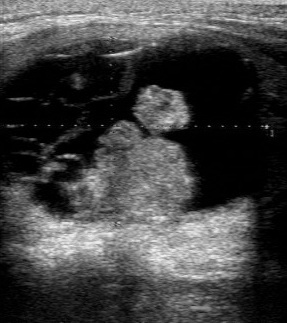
Thyroid sonogram, B-mode.
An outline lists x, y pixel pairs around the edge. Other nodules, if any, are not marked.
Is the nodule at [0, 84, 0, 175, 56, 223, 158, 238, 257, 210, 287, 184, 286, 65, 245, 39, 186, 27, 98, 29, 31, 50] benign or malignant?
It was benign on biopsy.